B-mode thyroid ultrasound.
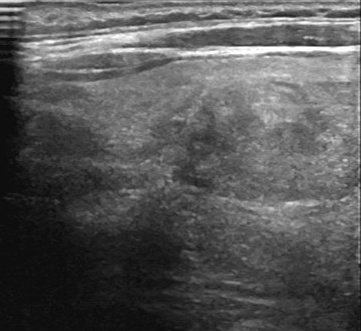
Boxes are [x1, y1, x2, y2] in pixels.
A nodule is marked at [169, 77, 360, 203]. Its width is about half of the image's. Benign on needle biopsy.